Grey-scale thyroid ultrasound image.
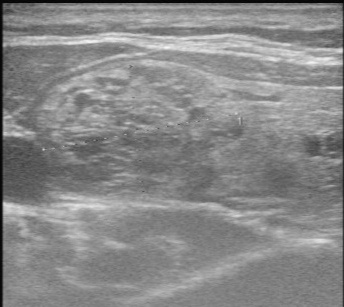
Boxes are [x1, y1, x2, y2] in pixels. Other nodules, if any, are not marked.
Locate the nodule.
[32, 66, 243, 200]
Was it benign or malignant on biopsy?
Needle biopsy: benign.